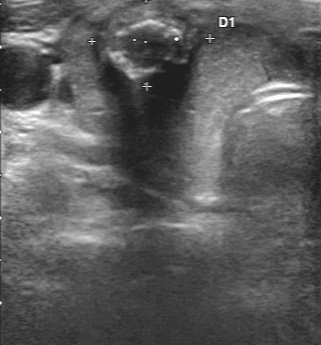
Thyroid sonogram, B-mode.
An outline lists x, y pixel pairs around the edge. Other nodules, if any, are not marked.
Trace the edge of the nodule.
[124, 0, 96, 22, 90, 32, 89, 58, 95, 85, 108, 101, 125, 114, 147, 122, 165, 120, 189, 86, 193, 69, 212, 36, 211, 28, 178, 1]
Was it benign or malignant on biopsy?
It was malignant on biopsy.